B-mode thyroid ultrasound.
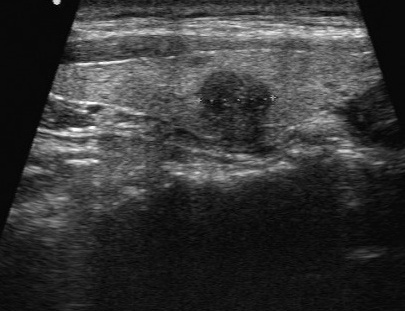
The image carries calipers.
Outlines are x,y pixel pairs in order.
Benign nodule (needle biopsy): [199,83,195,99,201,112,213,126,226,133,246,135,258,129,271,114,276,103,271,88,258,77,219,73,211,74].